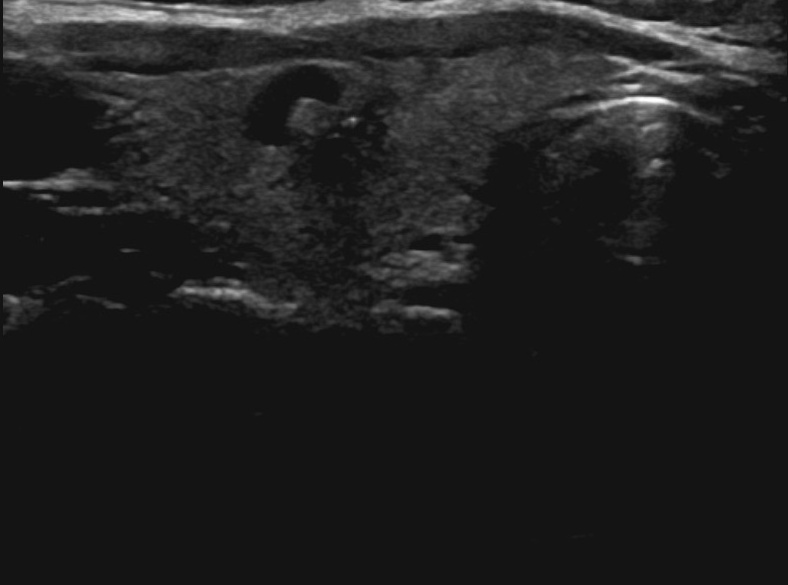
Grey-scale thyroid ultrasound image.
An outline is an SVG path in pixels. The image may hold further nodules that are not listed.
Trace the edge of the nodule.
M402 92L394 78L370 65L338 60L294 64L269 77L253 95L243 113V128L258 146L273 151L298 153L342 149L389 123L401 106Z
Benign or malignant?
Malignant.